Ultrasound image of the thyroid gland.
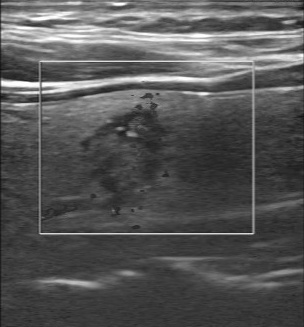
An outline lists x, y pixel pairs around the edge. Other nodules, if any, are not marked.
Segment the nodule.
[157, 105, 146, 104, 109, 112, 76, 144, 76, 156, 85, 175, 85, 186, 98, 191, 100, 206, 113, 215, 121, 216, 136, 210, 149, 199, 168, 193, 176, 183, 173, 129]
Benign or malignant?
Needle biopsy: malignant.